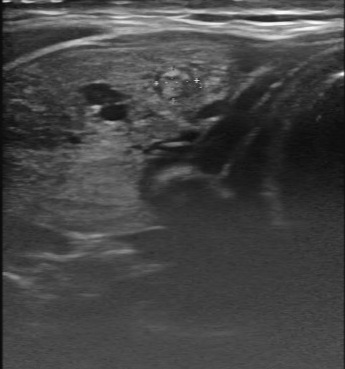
B-mode thyroid ultrasound.
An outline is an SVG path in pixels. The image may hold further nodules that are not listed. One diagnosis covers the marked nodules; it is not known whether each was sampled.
There are two marked nodules (left to right): M79 87L80 95L85 108L94 116L109 121H123L126 119L130 111L129 97L116 84L108 81H101L98 83L86 84Z; M154 71V93L157 99L168 108H187L220 101L229 92L232 83V70L228 63L205 57H176L158 64Z. The diagnosis recorded for this image is benign.